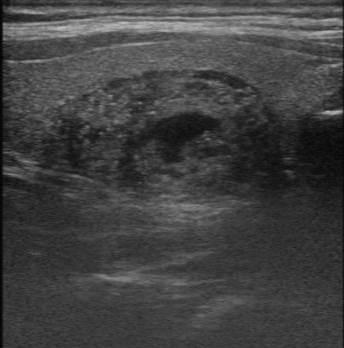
Grey-scale thyroid ultrasound image.
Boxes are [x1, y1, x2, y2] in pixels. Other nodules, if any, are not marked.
Finding: The nodule is at [58, 68, 283, 202].
Biopsy outcome: benign.